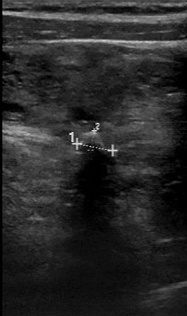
Thyroid sonogram, B-mode.
The image carries calipers.
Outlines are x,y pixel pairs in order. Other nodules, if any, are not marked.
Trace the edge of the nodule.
[74,133,72,139,73,145,81,149,86,154,95,157,106,154,109,148,109,142,103,131,99,129,88,129]
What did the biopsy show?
It was benign on biopsy.